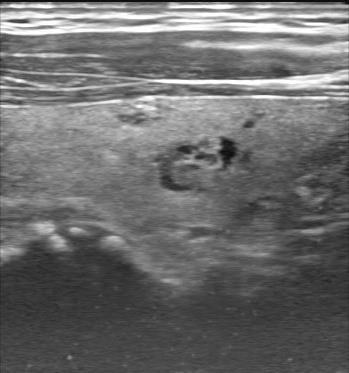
B-mode ultrasound of the thyroid.
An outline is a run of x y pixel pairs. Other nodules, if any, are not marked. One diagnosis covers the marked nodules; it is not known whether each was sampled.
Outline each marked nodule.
There are two marked nodules (left to right): 105 105 105 114 110 118 125 125 140 128 152 128 164 123 169 118 172 106 166 100 157 97 134 97 129 100 118 103 107 102; 255 150 235 136 224 133 203 133 194 137 166 143 155 150 150 160 150 173 161 186 170 191 212 191 249 170 256 157.
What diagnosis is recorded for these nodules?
The diagnosis recorded for this image is benign.